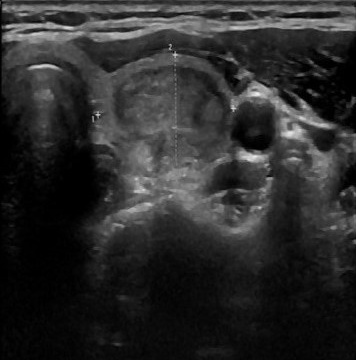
Still image from a thyroid ultrasound examination.
The image carries calipers.
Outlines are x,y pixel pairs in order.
Finding: The nodule is at [166,64,142,70,125,81,115,92,114,111,120,142,139,178,155,187,182,189,195,186,226,147,230,111,221,86,209,73,185,64].
Biopsy outcome: benign.